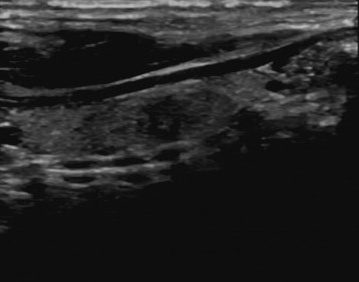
B-mode thyroid ultrasound.
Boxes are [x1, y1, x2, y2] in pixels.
nodule: [69, 84, 235, 159]
biopsy: benign